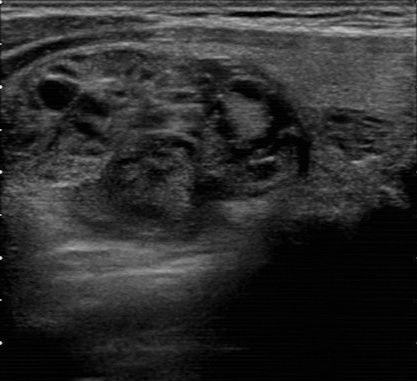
Thyroid sonogram, B-mode.
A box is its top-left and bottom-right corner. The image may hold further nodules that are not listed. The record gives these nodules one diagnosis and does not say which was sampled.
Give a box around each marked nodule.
Two nodules are marked, from left to right: (0, 46), (315, 246); (324, 109), (392, 156).
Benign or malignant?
One diagnosis is recorded for this image: malignant.